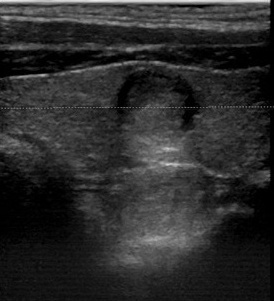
B-mode ultrasound of the thyroid.
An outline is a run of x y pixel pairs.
A thyroid nodule, benign on biopsy, at 125 77 114 93 112 112 117 127 128 142 145 145 166 145 178 139 191 126 197 103 189 84 171 74 159 71 141 72.